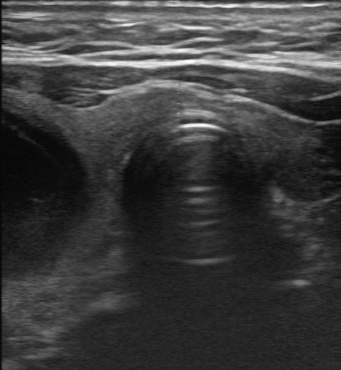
B-mode ultrasound of the thyroid.
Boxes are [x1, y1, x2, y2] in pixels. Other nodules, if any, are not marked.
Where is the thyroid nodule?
[0, 106, 87, 278]
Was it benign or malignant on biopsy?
Benign.